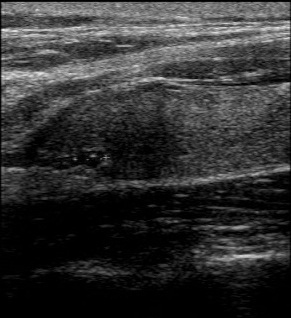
Grey-scale thyroid ultrasound image.
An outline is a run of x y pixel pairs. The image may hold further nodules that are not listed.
A thyroid nodule, malignant on biopsy, at 184 86 167 78 135 78 65 99 8 142 0 158 1 166 81 183 177 178 186 172 191 158.